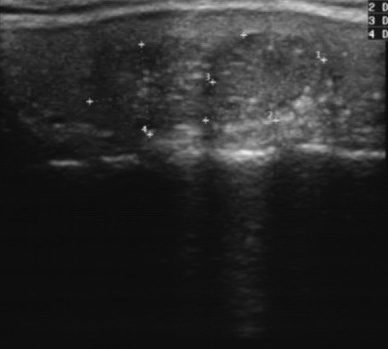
B-mode ultrasound of the thyroid.
The image carries calipers.
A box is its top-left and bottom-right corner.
Biopsy-proven malignant nodule at (72, 25), (344, 144). Its width is about two thirds of the image's.